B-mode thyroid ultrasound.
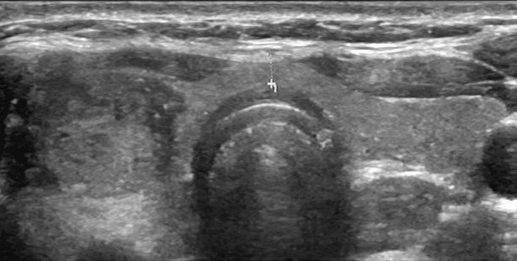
The image carries calipers.
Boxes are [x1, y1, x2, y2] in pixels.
Thyroid nodule: [23, 76, 182, 199]. It spans about a third of the image width. It was malignant on biopsy.